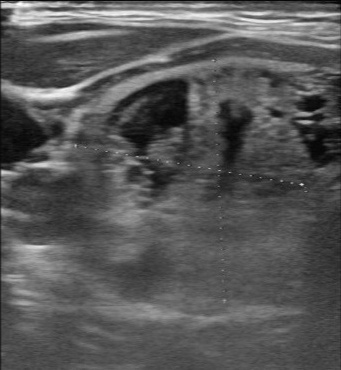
Neck ultrasound showing the thyroid, grey scale.
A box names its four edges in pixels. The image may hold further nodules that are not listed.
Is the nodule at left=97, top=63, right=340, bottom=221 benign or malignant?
Cytology from needle biopsy was benign.